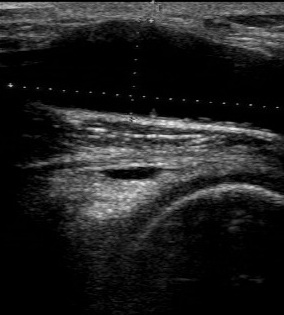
B-mode thyroid ultrasound.
Calipers have been placed.
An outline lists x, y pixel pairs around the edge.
A nodule is marked at [8, 67, 8, 83, 22, 97, 78, 120, 132, 126, 284, 125, 284, 61, 262, 50, 142, 20, 99, 18, 65, 26, 25, 46]. Biopsy result: benign.